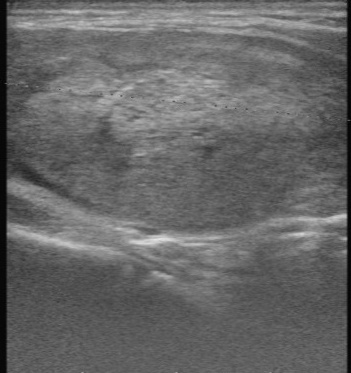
Grey-scale thyroid ultrasound image.
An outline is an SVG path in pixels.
Nodule: M10 62L3 126L15 161L110 224L153 232L291 226L329 205L346 173L345 80L329 58L236 33L76 31L28 40Z
Biopsy result: benign